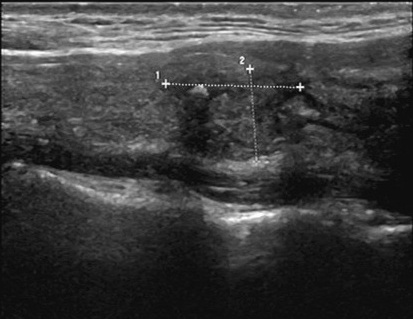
B-mode thyroid ultrasound.
The image carries calipers.
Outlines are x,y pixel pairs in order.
A nodule is marked at [167,75,164,90,169,127,175,141,187,152,222,164,261,164,283,157,296,144,303,117,303,81,297,72,289,68,188,68]. Cytology from needle biopsy was malignant.